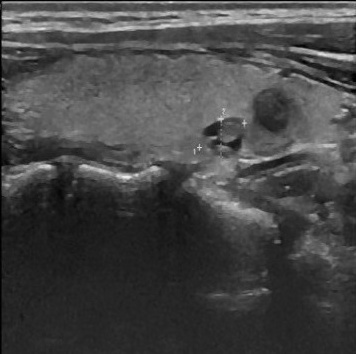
Thyroid sonogram, B-mode.
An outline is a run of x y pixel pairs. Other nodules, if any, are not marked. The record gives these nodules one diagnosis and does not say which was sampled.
A lobed area that may be several touching nodules is marked at 318 137 304 110 305 105 277 85 267 85 254 93 251 119 248 123 240 117 223 116 201 127 198 136 209 158 227 160 239 153 274 152 291 142 316 142. The diagnosis recorded for this image is benign.